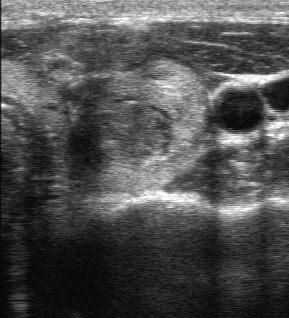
Neck ultrasound showing the thyroid, grey scale.
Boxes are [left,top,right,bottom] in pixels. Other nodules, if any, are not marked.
Biopsy-proven benign nodule at [60,89,183,180].